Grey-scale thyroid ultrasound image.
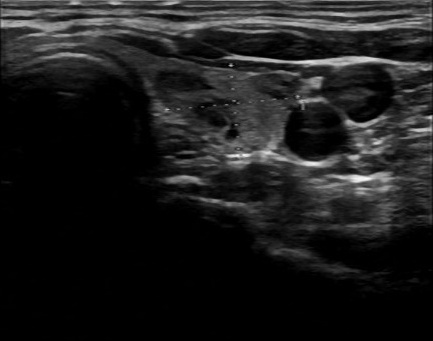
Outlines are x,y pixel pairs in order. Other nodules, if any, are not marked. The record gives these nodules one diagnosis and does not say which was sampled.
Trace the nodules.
Two nodules are marked, from left to right: [158,78,155,92,163,110,201,139,223,148,239,148,253,135,253,119,247,104,223,91,206,77,179,69,170,71]; [252,79,253,89,264,97,282,100,286,99,290,94,296,92,295,84,280,76,258,74,254,76].
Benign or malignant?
The diagnosis recorded for this image is benign.